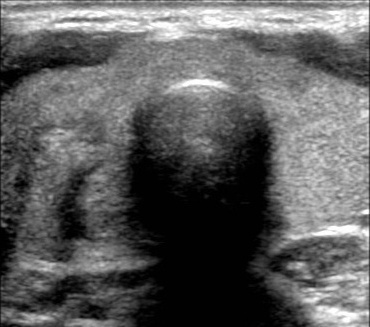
B-mode ultrasound of the thyroid.
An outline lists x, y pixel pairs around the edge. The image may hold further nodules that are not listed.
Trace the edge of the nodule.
[33, 137, 30, 145, 32, 159, 57, 173, 74, 174, 84, 172, 96, 167, 99, 160, 96, 142, 80, 128, 60, 121, 46, 126]
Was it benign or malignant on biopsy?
Benign.